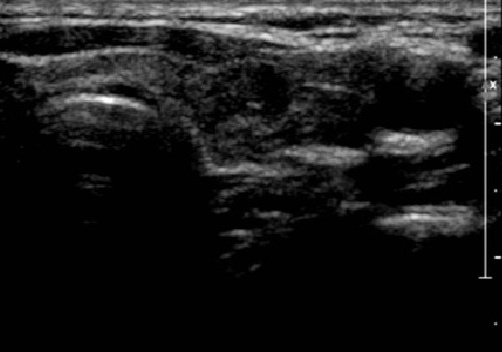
B-mode ultrasound of the thyroid.
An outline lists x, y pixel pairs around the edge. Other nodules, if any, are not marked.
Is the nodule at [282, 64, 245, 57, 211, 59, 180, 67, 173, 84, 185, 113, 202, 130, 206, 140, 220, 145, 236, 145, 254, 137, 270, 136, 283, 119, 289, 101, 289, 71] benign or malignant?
Needle biopsy: malignant.